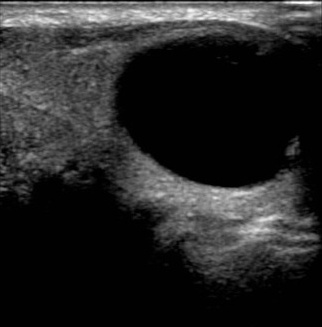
Grey-scale thyroid ultrasound image.
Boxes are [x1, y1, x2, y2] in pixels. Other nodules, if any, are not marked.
{"nodules": [{"box": [109, 17, 320, 195]}], "biopsy": "benign"}